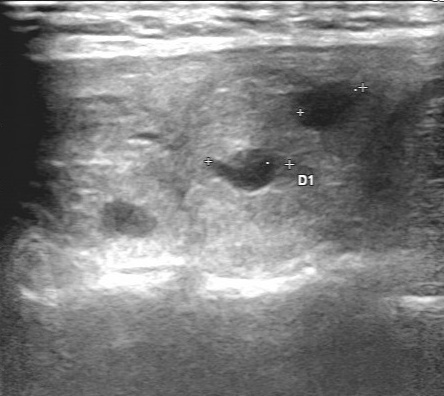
Still image from a thyroid ultrasound examination.
The image carries calipers.
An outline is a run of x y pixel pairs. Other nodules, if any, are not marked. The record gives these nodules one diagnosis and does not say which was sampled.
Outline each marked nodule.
There are two marked nodules (left to right): 96 220 105 237 126 241 146 241 157 233 159 211 145 200 116 197 104 208; 368 89 335 76 238 69 218 82 184 125 167 208 173 239 188 260 213 269 250 268 301 255 341 232 385 150 388 124.
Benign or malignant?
One diagnosis is recorded for this image: benign.